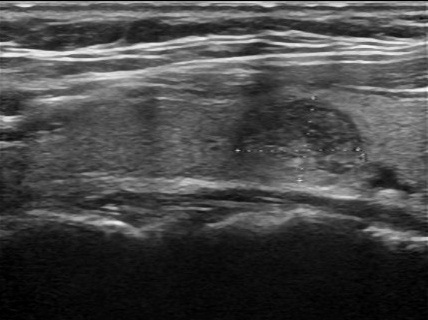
Grey-scale thyroid ultrasound image.
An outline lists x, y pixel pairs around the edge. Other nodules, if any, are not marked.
{"nodules": [{"outline": [228, 134, 230, 150, 243, 163, 247, 172, 277, 185, 329, 188, 343, 174, 359, 169, 365, 161, 363, 138, 351, 117, 331, 101, 306, 95, 278, 94, 251, 105, 234, 122]}], "biopsy": "benign"}